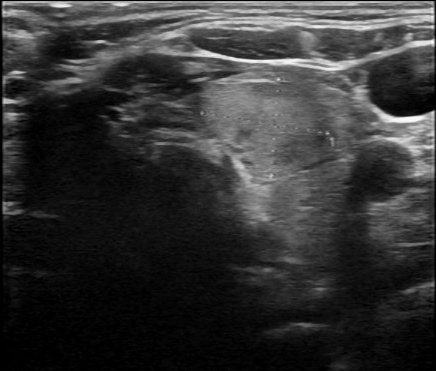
B-mode ultrasound of the thyroid.
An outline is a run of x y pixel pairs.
Location: 205 94 199 119 206 132 247 173 269 178 295 175 326 164 333 153 336 129 319 93 304 80 284 72 244 73 213 84
Cytology: benign